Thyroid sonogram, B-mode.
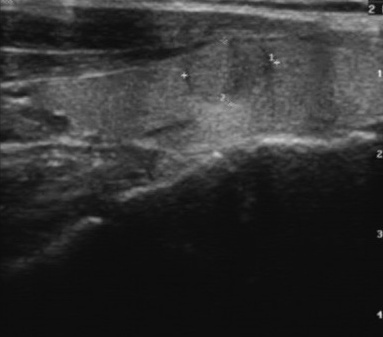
The image carries calipers.
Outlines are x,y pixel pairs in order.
A focal thyroid nodule is seen at [221,40,204,46,195,55,188,69,188,87,198,99,234,106,246,101,265,88,278,71,275,58,260,48,242,42]. Needle biopsy: benign.